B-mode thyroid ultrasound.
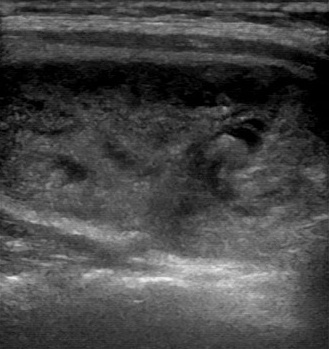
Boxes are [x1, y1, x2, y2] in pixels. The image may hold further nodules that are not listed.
{"nodules": [{"box": [0, 58, 329, 269]}], "biopsy": "benign"}